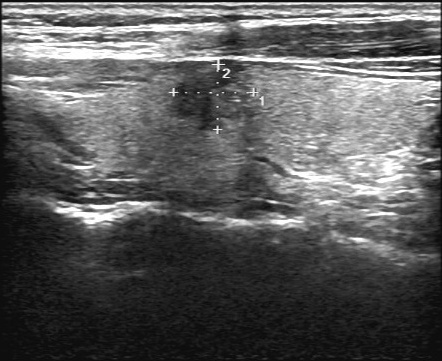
Neck ultrasound showing the thyroid, grey scale.
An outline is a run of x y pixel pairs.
Biopsy-proven malignant nodule at 176 81 173 94 180 113 184 119 201 126 217 130 237 127 249 120 258 111 259 98 251 82 239 72 221 66 208 67 187 72.